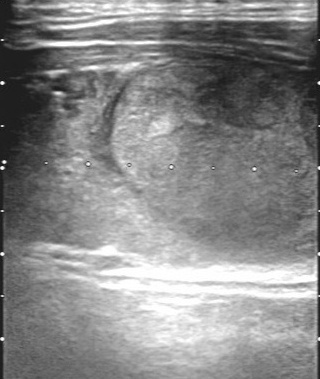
B-mode ultrasound of the thyroid.
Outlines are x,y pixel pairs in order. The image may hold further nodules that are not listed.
Biopsy-proven benign nodule at [101,90,84,140,101,174,152,219,230,246,274,245,299,236,318,204,313,109,282,70,261,59,163,54,127,66].